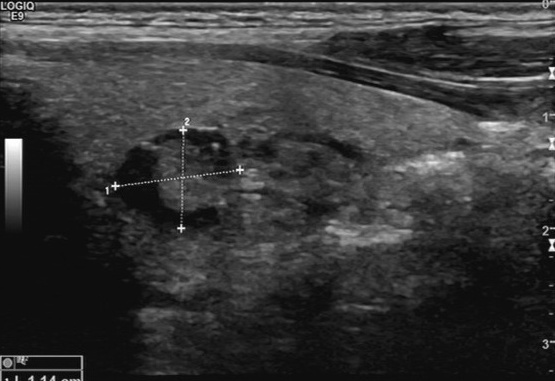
B-mode ultrasound of the thyroid.
Calipers are visible.
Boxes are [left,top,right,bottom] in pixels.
Finding: A nodule is marked at [109,126,378,247]. Its width is about half of the image's.
Biopsy outcome: benign.